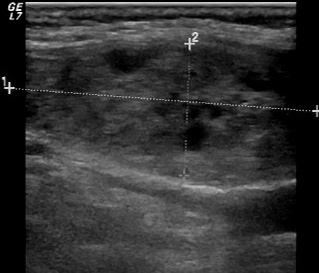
Neck ultrasound showing the thyroid, grey scale.
The image carries calipers.
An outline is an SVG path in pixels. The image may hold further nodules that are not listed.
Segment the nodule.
M25 55L19 95L26 125L85 156L209 188L299 179L293 52L166 40Z
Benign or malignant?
Benign.